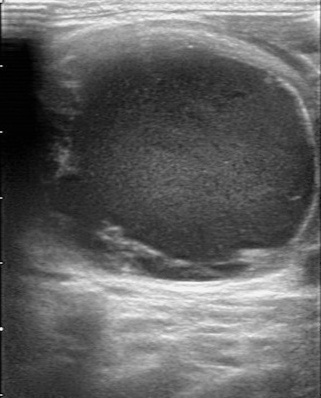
B-mode ultrasound of the thyroid.
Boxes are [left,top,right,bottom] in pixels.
Ultrasound: A nodule is marked at [16,35,320,281].
Biopsy: benign.